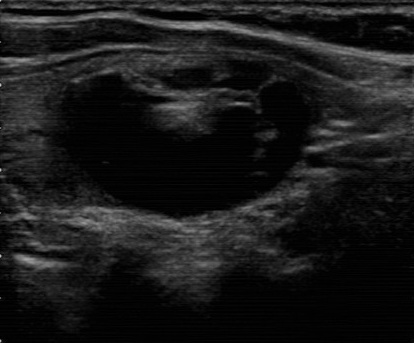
B-mode ultrasound of the thyroid.
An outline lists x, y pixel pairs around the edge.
Benign nodule (needle biopsy): [315, 86, 304, 70, 278, 61, 183, 61, 86, 74, 53, 88, 44, 106, 56, 152, 76, 179, 149, 213, 201, 216, 248, 206, 297, 171, 314, 123]. Its width is about two thirds of the image's.